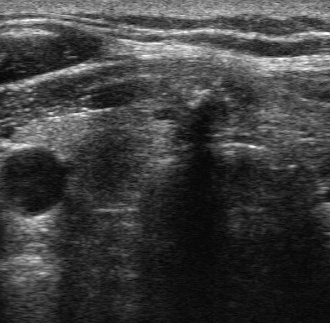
B-mode ultrasound of the thyroid.
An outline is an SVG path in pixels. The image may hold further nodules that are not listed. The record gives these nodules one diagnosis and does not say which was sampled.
Nodule 1: M124 110L111 111L101 118L85 134L81 145L80 175L87 200L99 208L117 209L128 200L139 183L148 153V137L144 125L136 115Z
Nodule 2: M154 110L153 121L168 120L174 130L171 141L181 146L195 148L213 143L247 144L256 139L259 103L252 91L239 84L221 81H188L174 96Z
Recorded diagnosis: malignant (for the image as a whole)